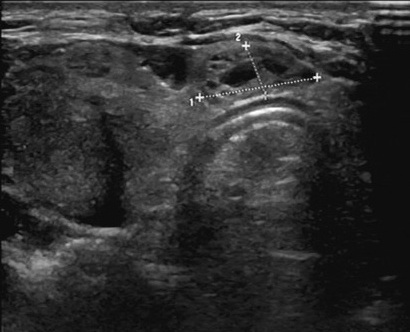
Neck ultrasound showing the thyroid, grey scale.
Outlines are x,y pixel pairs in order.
A focal thyroid nodule is seen at [209,69,209,86,212,95,228,101,246,100,267,94,295,90,306,85,311,79,305,65,301,62,291,59,278,51,251,46,231,48,222,52,211,62]. It spans about a quarter of the image width. Biopsy result: malignant.